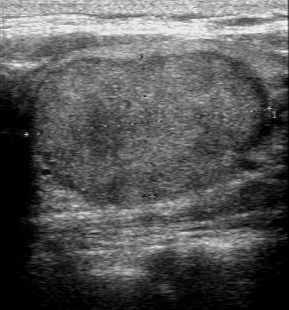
B-mode thyroid ultrasound.
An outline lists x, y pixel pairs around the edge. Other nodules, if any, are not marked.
{"nodules": [{"outline": [277, 103, 260, 74, 223, 50, 80, 53, 37, 69, 27, 90, 26, 114, 41, 177, 92, 207, 147, 208, 260, 173, 278, 147]}], "biopsy": "malignant"}